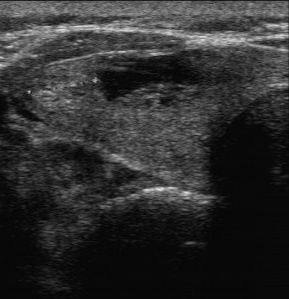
Grey-scale thyroid ultrasound image.
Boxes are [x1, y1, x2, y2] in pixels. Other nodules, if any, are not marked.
Findings: Thyroid nodule: [86, 43, 263, 114].
Cytology: benign.